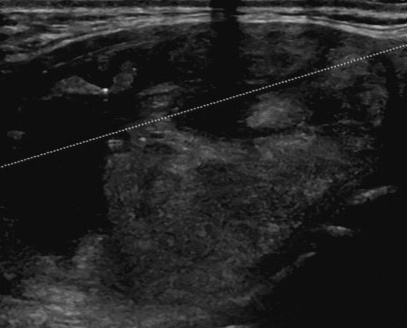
B-mode thyroid ultrasound.
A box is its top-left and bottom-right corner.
nodule: (0, 22), (403, 302)
biopsy: benign